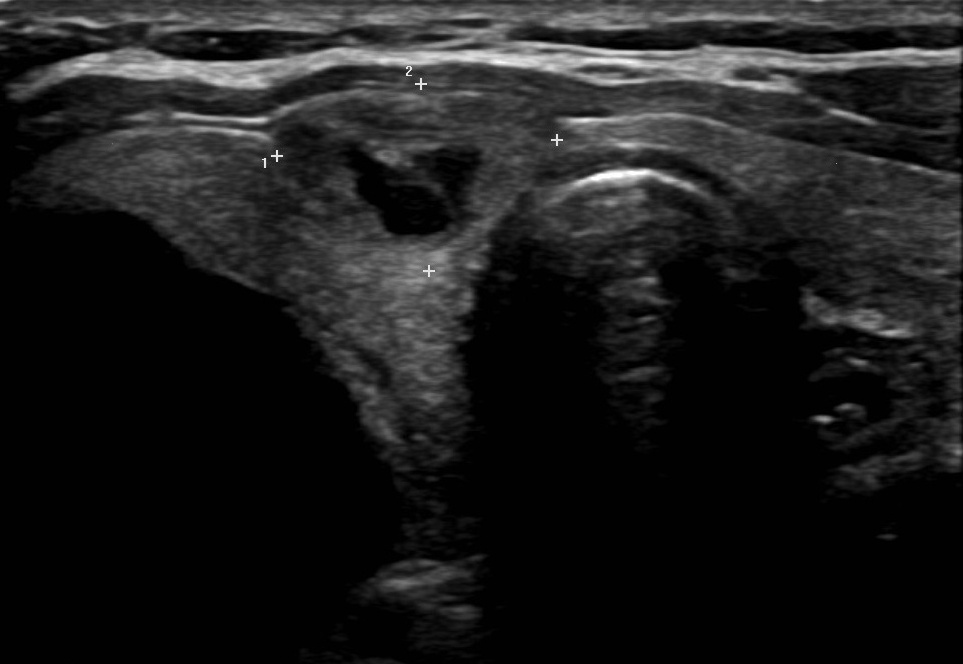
Grey-scale thyroid ultrasound image.
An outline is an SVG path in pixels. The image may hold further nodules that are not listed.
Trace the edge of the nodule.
M260 124L270 146V176L314 234L345 265L387 279H424L455 269L511 213L555 145L582 137L545 100L471 87L323 91L264 112Z
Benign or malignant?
Cytology from needle biopsy was benign.